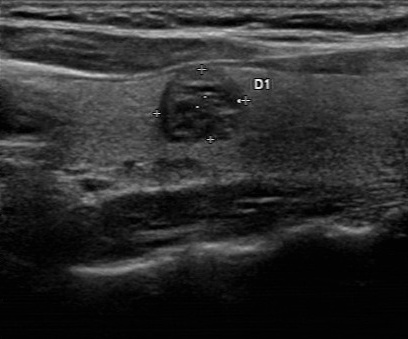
B-mode ultrasound of the thyroid.
The image carries calipers.
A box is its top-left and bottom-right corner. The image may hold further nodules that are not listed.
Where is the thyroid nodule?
(155, 62), (251, 148)
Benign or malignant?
Biopsy result: benign.